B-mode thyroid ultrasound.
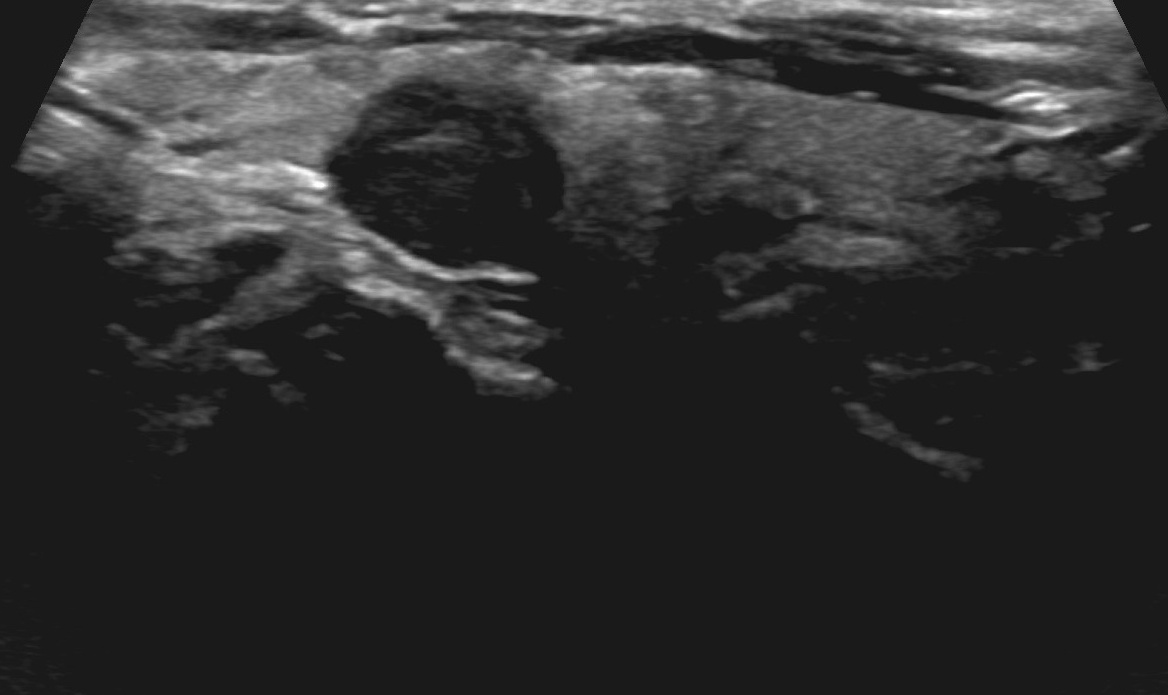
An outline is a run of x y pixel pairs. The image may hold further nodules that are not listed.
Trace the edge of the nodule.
334 137 329 184 339 206 373 242 407 261 456 273 502 271 534 264 568 241 578 214 568 156 536 111 502 89 457 80 397 83 357 109
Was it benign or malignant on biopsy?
Needle biopsy: benign.